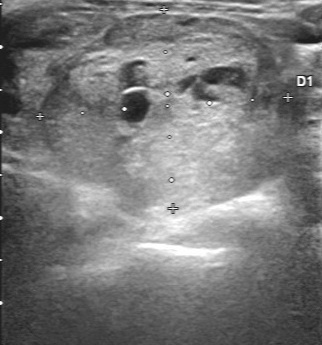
Still image from a thyroid ultrasound examination.
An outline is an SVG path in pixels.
Thyroid nodule: M43 64L32 124L55 178L94 190L135 222L177 223L257 194L289 177L301 156L306 62L258 24L224 14L132 10L68 40Z. Cytology from needle biopsy was malignant.